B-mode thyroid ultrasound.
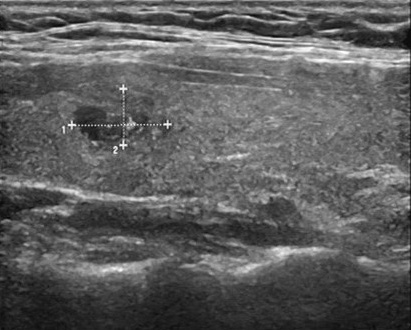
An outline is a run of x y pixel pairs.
Malignant nodule (needle biopsy): 69 110 74 125 81 134 90 140 102 143 121 141 146 130 151 118 145 111 105 104 78 104.